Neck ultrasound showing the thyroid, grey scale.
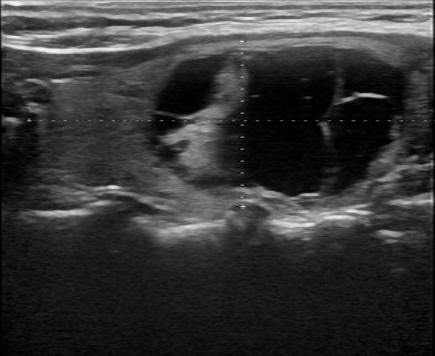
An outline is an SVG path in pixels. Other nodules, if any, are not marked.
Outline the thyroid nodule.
M145 112L147 145L157 163L189 193L233 208L343 202L389 182L421 158L435 131L430 97L407 59L386 45L338 37L243 38L184 47L165 59Z
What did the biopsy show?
Benign.